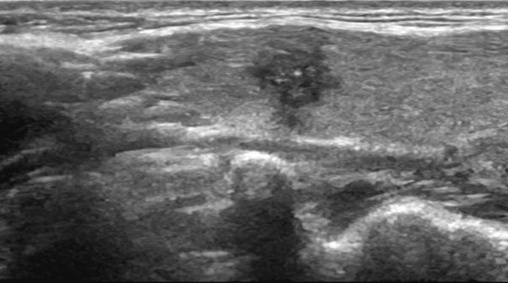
Neck ultrasound showing the thyroid, grey scale.
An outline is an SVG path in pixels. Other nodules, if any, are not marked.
Ultrasound: Thyroid nodule: M283 35L257 46L253 58L240 73V81L271 94L265 104L274 109L263 121L304 135L311 131L312 119L318 110L330 103L326 97L342 91L346 83L343 76L334 75L330 57L321 48L319 41L302 34Z. It spans about a fifth of the image width.
Biopsy: malignant.